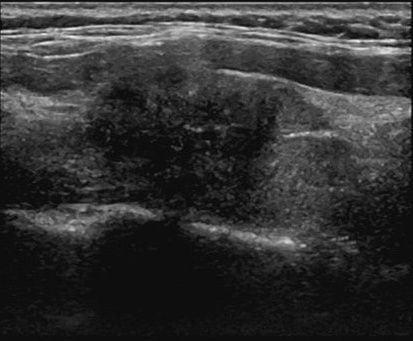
Neck ultrasound showing the thyroid, grey scale.
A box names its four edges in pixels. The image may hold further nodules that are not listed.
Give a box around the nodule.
left=81, top=65, right=287, bottom=237
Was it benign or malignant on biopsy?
Cytology from needle biopsy was malignant.